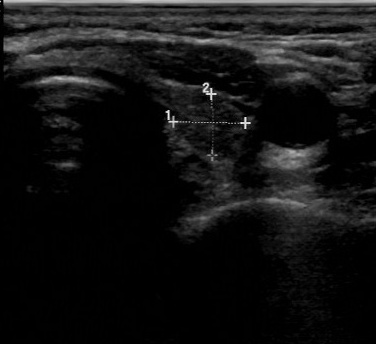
Neck ultrasound showing the thyroid, grey scale.
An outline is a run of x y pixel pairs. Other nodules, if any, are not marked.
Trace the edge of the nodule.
206 94 183 105 175 118 174 137 180 145 197 158 210 159 227 154 236 148 244 135 246 120 240 106 226 99
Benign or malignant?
Benign.